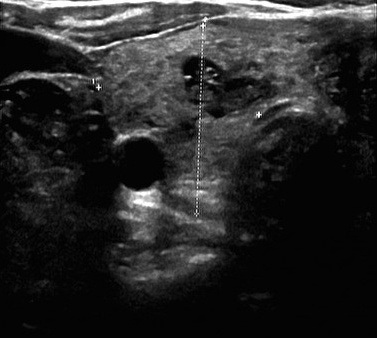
Grey-scale thyroid ultrasound image.
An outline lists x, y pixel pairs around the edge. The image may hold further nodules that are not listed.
{"nodules": [{"outline": [288, 61, 271, 45, 245, 38, 200, 41, 169, 50, 140, 78, 141, 96, 160, 120, 183, 134, 204, 138, 255, 127, 287, 96, 291, 84]}], "biopsy": "benign"}